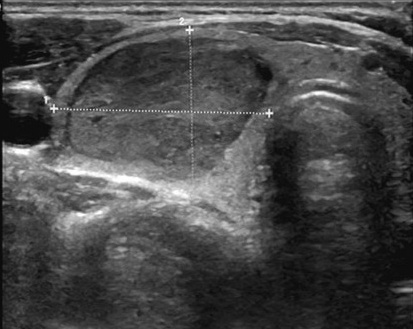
Grey-scale thyroid ultrasound image.
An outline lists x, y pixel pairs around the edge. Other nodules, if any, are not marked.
{"nodules": [{"outline": [268, 65, 240, 42, 208, 34, 153, 38, 123, 46, 97, 63, 75, 89, 69, 106, 67, 142, 73, 152, 123, 175, 178, 179, 205, 175, 219, 166, 268, 98]}], "biopsy": "benign"}